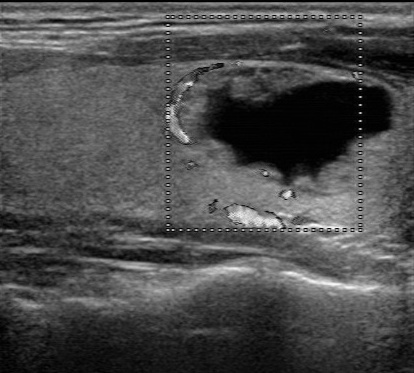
Still image from a thyroid ultrasound examination.
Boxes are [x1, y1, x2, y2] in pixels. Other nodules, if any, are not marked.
{"nodules": [{"box": [165, 61, 406, 192]}], "biopsy": "benign"}